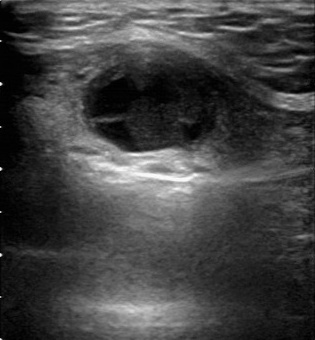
Neck ultrasound showing the thyroid, grey scale.
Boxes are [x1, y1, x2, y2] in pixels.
A thyroid nodule, benign on biopsy, at [78, 47, 221, 153].